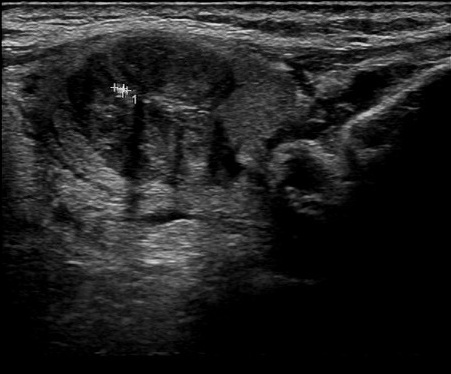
B-mode thyroid ultrasound.
Calipers have been placed.
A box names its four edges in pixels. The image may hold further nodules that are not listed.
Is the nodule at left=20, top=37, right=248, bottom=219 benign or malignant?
It was malignant on biopsy.